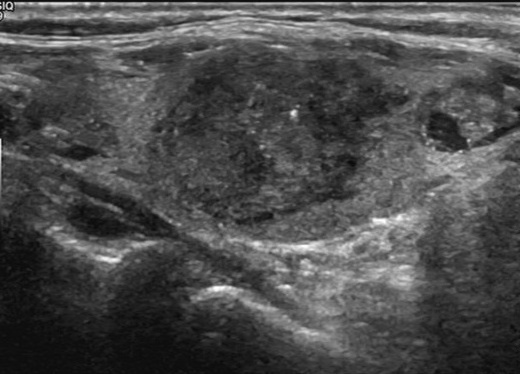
B-mode thyroid ultrasound.
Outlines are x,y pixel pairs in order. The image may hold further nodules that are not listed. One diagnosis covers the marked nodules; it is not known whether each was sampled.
Location 1: [137,107,138,168,170,198,255,228,332,213,350,200,403,126,414,86,374,65,305,51,208,53,175,66]
Location 2: [509,87,499,78,458,75,437,85,425,97,417,125,422,148,441,153,471,154,506,130]
Diagnosis: malignant (for the image as a whole)